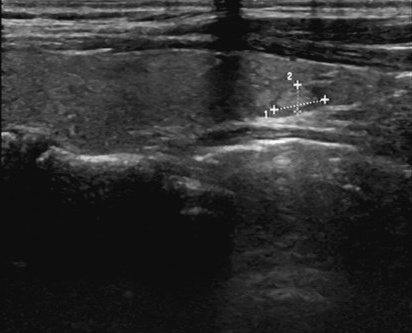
Still image from a thyroid ultrasound examination.
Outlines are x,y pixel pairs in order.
Nodule: [272,107,284,116,296,115,310,111,320,106,327,97,318,89,307,86,294,85,279,93,276,96]
Recorded diagnosis: benign